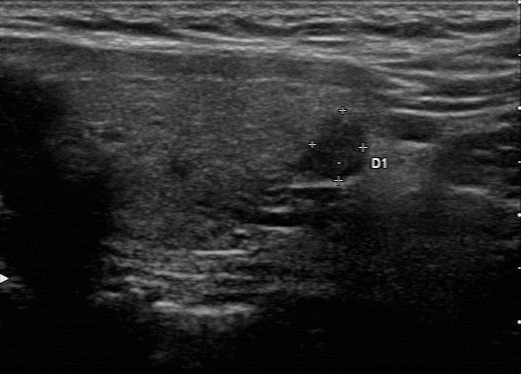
Still image from a thyroid ultrasound examination.
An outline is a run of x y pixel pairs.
Finding: There is a thyroid nodule at 367 118 354 108 328 108 317 123 308 144 298 156 287 161 283 168 307 182 342 182 352 179 364 170 371 157 371 133.
Biopsy outcome: malignant.